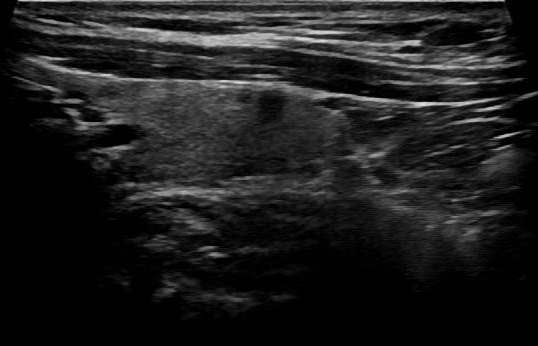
Thyroid sonogram, B-mode.
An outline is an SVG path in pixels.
Thyroid nodule: M236 97L246 103L252 105L255 108L258 115V125L272 128L280 124L285 114L287 105V98L283 90L277 88H262L255 90L243 88Z. The diagnosis on record is malignant.